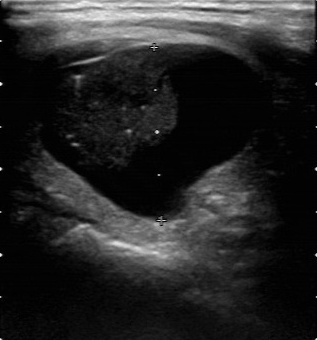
B-mode thyroid ultrasound.
The image carries calipers.
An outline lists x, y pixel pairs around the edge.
Finding: A nodule is marked at [63, 66, 31, 94, 30, 138, 47, 160, 137, 220, 164, 227, 181, 221, 195, 186, 250, 149, 264, 124, 264, 73, 225, 47, 140, 40]. Its width is about three quarters of the image's.
Biopsy outcome: benign.